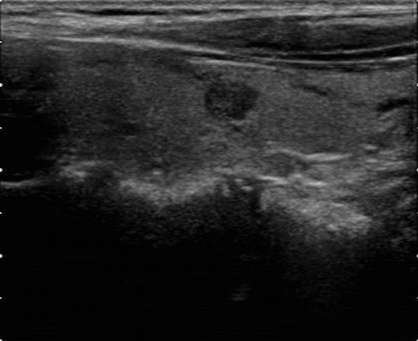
Neck ultrasound showing the thyroid, grey scale.
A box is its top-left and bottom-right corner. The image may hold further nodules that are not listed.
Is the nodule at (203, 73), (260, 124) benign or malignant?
Biopsy result: malignant.